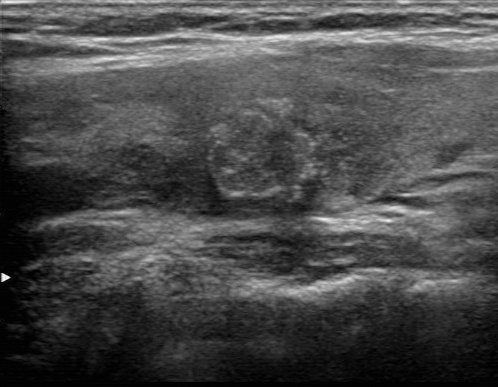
Thyroid sonogram, B-mode.
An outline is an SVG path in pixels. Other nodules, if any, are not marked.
A nodule is marked at M211 133L204 161L211 183L228 198L261 200L276 195L292 200L306 199L316 194L330 168L329 146L324 135L295 118L299 101L295 97H247L230 118Z. It was malignant on biopsy.